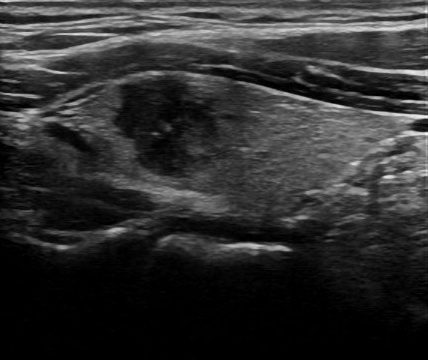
B-mode ultrasound of the thyroid.
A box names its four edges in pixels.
Findings: A focal thyroid nodule is seen at left=111, top=71, right=232, bottom=186.
Cytology: malignant.